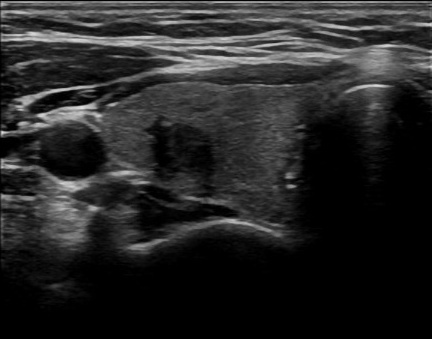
B-mode ultrasound of the thyroid.
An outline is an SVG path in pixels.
Location: M142 125L140 130L144 136L145 144L151 151L146 166L158 184L182 196L210 199L218 190L215 184V175L221 144L217 136L183 117L161 113Z
Cytology: malignant